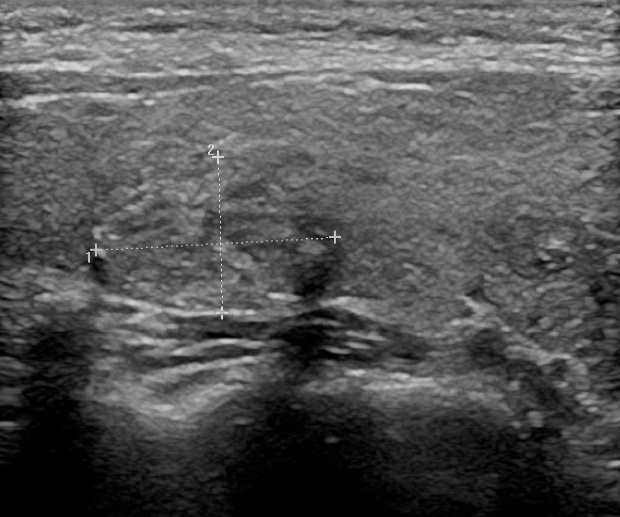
Still image from a thyroid ultrasound examination.
Calipers are visible.
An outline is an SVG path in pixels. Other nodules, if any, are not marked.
Ultrasound: Thyroid nodule: M86 208L84 245L93 271L108 289L132 300L203 313L280 314L314 306L348 286L350 263L336 230L293 208L267 172L210 155L171 160L112 181Z.
Biopsy: benign.